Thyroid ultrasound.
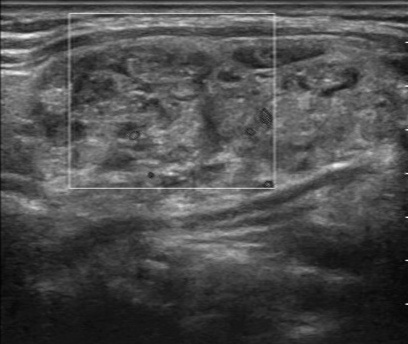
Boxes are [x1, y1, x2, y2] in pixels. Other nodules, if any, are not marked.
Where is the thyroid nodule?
[24, 32, 407, 208]
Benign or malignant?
Benign.